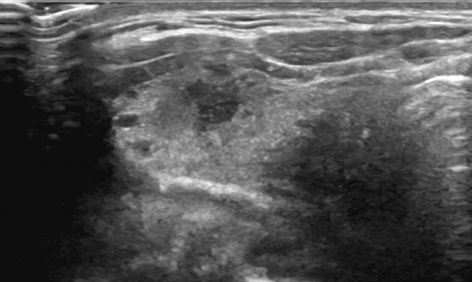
Thyroid sonogram, B-mode.
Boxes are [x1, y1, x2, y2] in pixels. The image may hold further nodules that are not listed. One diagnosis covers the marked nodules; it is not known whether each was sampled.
{"nodules": [{"box": [184, 75, 239, 121]}, {"box": [268, 108, 433, 218]}], "recorded_diagnosis": "malignant"}